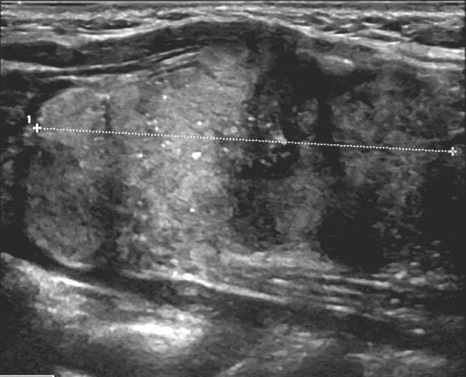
B-mode ultrasound of the thyroid.
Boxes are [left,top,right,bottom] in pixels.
Malignant nodule (needle biopsy): [17,50,458,272].